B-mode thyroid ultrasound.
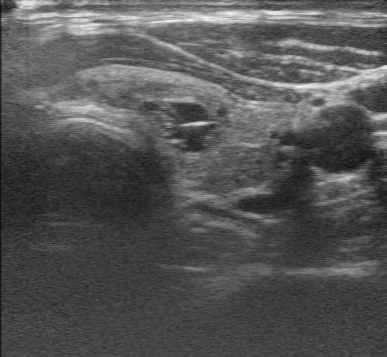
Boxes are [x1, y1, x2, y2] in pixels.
Ultrasound: The nodule is at [161, 95, 219, 154].
Biopsy: benign.